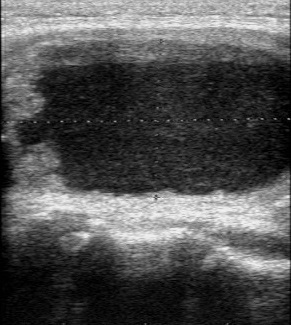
Grey-scale thyroid ultrasound image.
Calipers have been placed.
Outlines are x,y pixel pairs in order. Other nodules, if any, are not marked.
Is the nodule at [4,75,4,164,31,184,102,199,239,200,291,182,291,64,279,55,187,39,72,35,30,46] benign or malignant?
It was benign on biopsy.